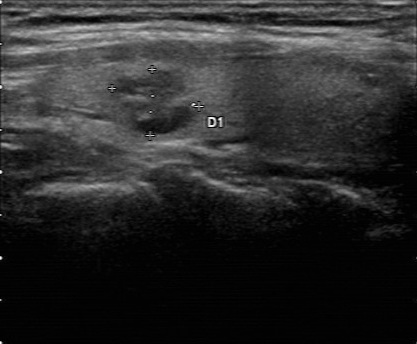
B-mode thyroid ultrasound.
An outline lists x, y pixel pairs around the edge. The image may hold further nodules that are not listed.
{"nodules": [{"outline": [120, 74, 110, 86, 111, 99, 117, 116, 138, 137, 157, 138, 172, 134, 182, 129, 198, 108, 196, 88, 187, 78, 172, 69, 145, 67]}], "biopsy": "malignant"}